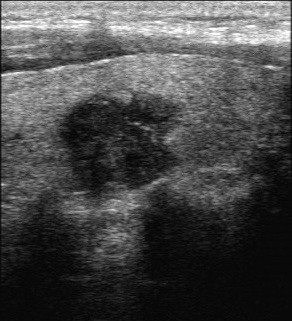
Grey-scale thyroid ultrasound image.
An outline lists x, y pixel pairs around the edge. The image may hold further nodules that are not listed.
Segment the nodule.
[184, 105, 172, 97, 139, 89, 106, 88, 81, 96, 59, 112, 57, 133, 79, 196, 89, 205, 120, 198, 157, 183, 184, 162, 175, 141, 168, 139, 172, 130, 183, 124]
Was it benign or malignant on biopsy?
Biopsy result: malignant.